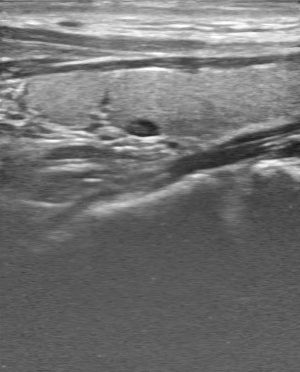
Neck ultrasound showing the thyroid, grey scale.
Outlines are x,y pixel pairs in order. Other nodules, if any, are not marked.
Benign nodule: [122,123,123,130,133,137,151,139,163,135,163,130,159,124,140,115,134,116].